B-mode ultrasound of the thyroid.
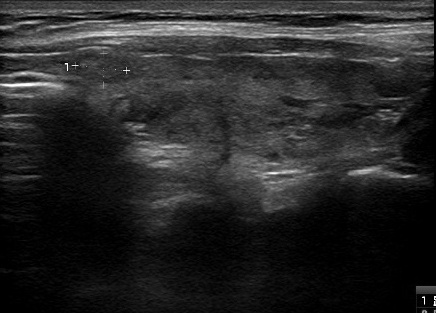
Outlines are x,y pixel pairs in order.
A nodule is marked at [71,70,81,80,96,87,113,87,126,81,133,73,129,58,119,51,106,49,85,50,73,57]. Needle biopsy: benign.